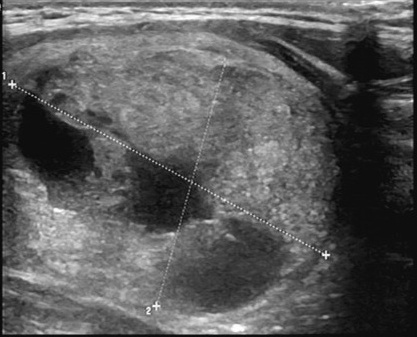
Grey-scale thyroid ultrasound image.
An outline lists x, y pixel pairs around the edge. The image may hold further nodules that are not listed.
{"nodules": [{"outline": [35, 65, 15, 84, 9, 108, 11, 182, 45, 244, 73, 271, 140, 311, 181, 318, 247, 311, 310, 273, 333, 202, 330, 130, 318, 91, 277, 54, 214, 34, 116, 34]}], "biopsy": "benign"}